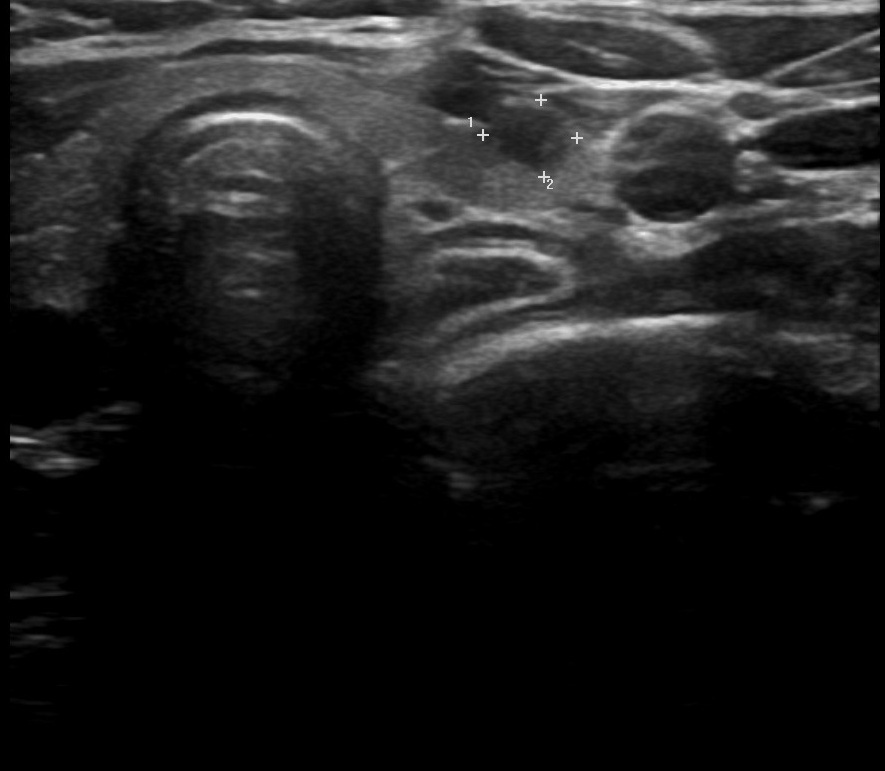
B-mode ultrasound of the thyroid.
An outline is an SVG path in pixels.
A small thyroid nodule at M476 119L479 145L500 160L538 174L565 166L580 151L582 135L580 113L557 100H513L482 107Z, recorded as benign.